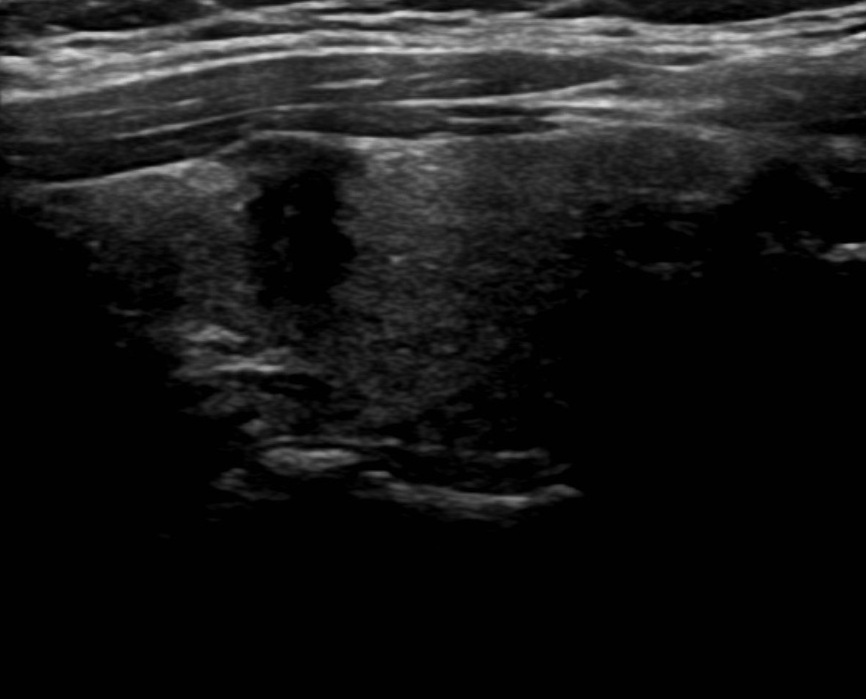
B-mode ultrasound of the thyroid.
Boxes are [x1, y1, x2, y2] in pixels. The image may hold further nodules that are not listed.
{"nodules": [{"box": [218, 134, 367, 366]}], "biopsy": "malignant"}